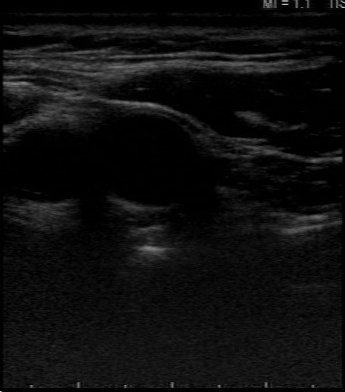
Thyroid sonogram, B-mode.
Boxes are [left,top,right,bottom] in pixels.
A thyroid nodule, benign on biopsy, at [5,113,192,210].